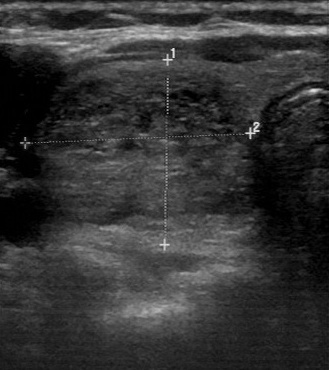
Neck ultrasound showing the thyroid, grey scale.
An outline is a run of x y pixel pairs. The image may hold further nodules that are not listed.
Finding: Thyroid nodule: 242 96 225 79 204 73 95 80 53 104 36 140 39 158 51 163 165 164 212 181 229 174 244 148. Its width is about two thirds of the image's.
Biopsy outcome: benign.